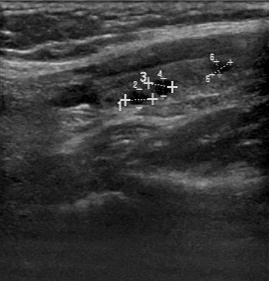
Thyroid sonogram, B-mode.
Calipers are visible.
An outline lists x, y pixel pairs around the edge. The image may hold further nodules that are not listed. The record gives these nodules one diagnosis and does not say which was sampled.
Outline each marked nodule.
Two nodules are marked, from left to right: [172, 81, 168, 77, 147, 78, 129, 86, 122, 96, 119, 104, 127, 106, 130, 104, 152, 103, 159, 101, 172, 91]; [233, 62, 226, 58, 207, 61, 204, 65, 204, 74, 211, 81, 221, 81, 229, 76, 232, 69].
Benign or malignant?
One diagnosis is recorded for this image: benign.